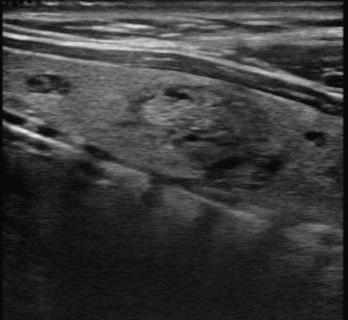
Still image from a thyroid ultrasound examination.
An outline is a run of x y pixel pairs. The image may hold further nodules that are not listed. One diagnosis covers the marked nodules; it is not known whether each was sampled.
Ultrasound: Four nodules are marked, from left to right: 29 86 36 97 47 100 74 94 69 77 60 75 32 77; 131 122 152 143 220 148 260 138 265 117 251 103 229 92 185 88 150 93; 283 172 275 154 260 150 235 156 206 168 200 180 224 192 262 190; 309 127 300 139 319 148 325 130.
Diagnosis: benign, recorded for the image as a whole.